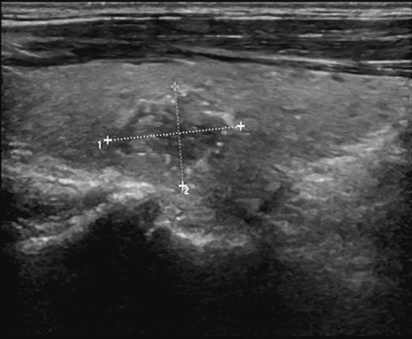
Still image from a thyroid ultrasound examination.
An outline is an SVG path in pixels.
A nodule is marked at M252 133L214 78L198 77L159 93L131 87L118 91L115 110L102 125L99 166L147 185L158 197L177 200L212 179L230 147L239 138Z. It was malignant on biopsy.